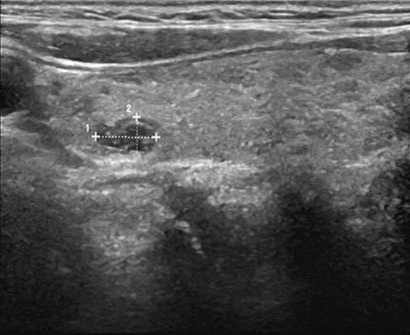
Grey-scale thyroid ultrasound image.
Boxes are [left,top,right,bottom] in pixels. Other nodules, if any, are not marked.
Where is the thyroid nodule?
[89,117,167,159]
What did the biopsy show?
Benign.